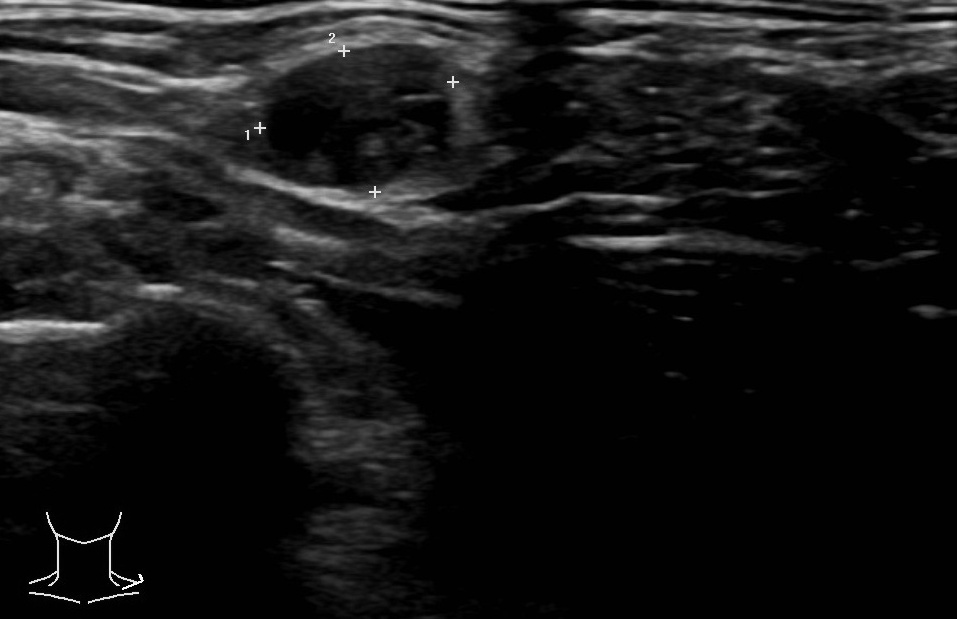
Neck ultrasound showing the thyroid, grey scale.
The image carries calipers.
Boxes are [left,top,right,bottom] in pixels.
There is a thyroid nodule at [245,35,453,197]. It was benign on biopsy.